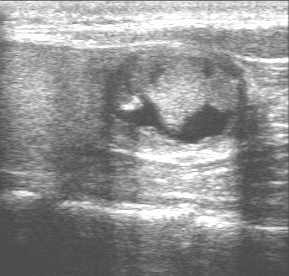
B-mode ultrasound of the thyroid.
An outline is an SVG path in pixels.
Benign nodule (needle biopsy): M112 70L110 95L121 116L185 139L200 138L214 132L234 113L241 99L242 82L236 66L209 51L181 47L139 48L122 56Z. It spans about half of the image width.